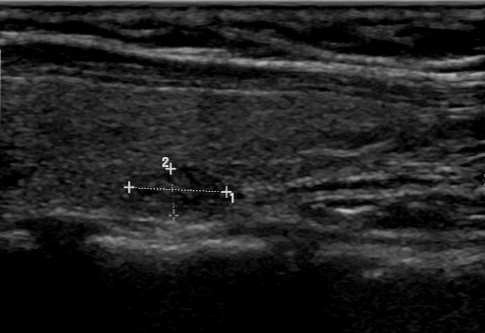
B-mode ultrasound of the thyroid.
Calipers are visible.
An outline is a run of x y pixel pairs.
There is a thyroid nodule at 121 180 120 186 125 205 128 209 139 214 178 222 212 222 220 218 228 208 229 192 225 182 195 165 182 163 151 165 129 172. Benign on needle biopsy.